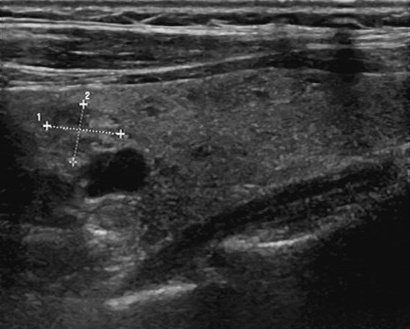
Thyroid sonogram, B-mode.
The image carries calipers.
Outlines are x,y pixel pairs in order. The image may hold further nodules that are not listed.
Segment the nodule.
[46,112,45,137,63,167,70,186,79,197,89,201,106,195,139,191,151,177,149,156,117,119,81,108,55,108]
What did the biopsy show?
Benign.